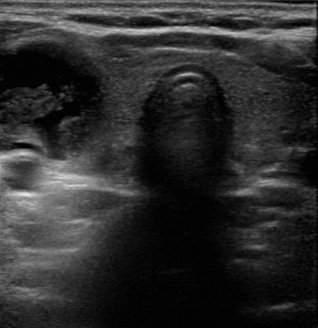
B-mode thyroid ultrasound.
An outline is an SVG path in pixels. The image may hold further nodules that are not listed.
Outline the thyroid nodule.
M0 48V154L23 150L52 160L79 155L87 144L101 135L105 120L106 71L91 57L67 42L47 37L29 38L10 49Z
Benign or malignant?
It was benign on biopsy.